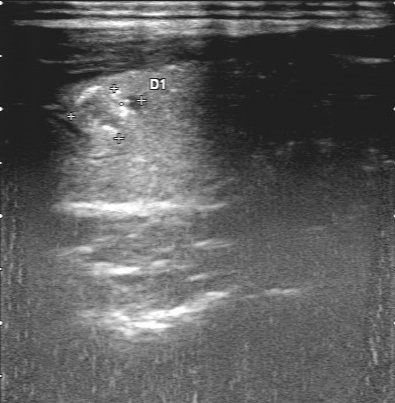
Thyroid sonogram, B-mode.
Calipers have been placed.
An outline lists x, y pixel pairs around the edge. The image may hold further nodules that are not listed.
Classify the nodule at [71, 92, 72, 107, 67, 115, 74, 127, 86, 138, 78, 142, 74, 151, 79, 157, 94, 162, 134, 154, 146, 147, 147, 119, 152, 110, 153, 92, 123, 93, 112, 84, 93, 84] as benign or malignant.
Biopsy result: malignant.